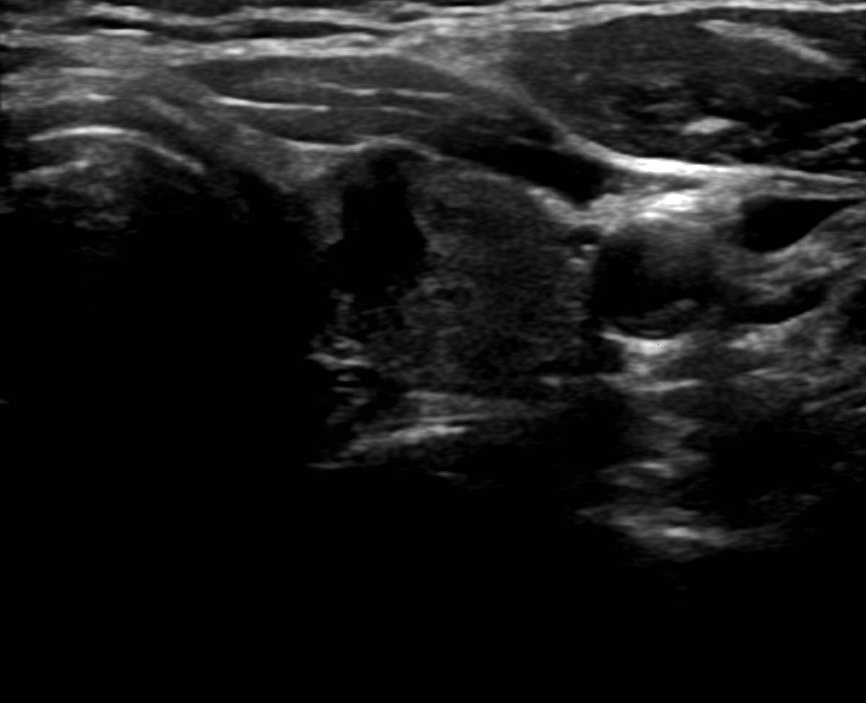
Neck ultrasound showing the thyroid, grey scale.
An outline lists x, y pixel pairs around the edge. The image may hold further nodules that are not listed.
{"nodules": [{"outline": [370, 145, 339, 176, 333, 244, 321, 269, 337, 291, 343, 326, 366, 355, 418, 363, 418, 333, 401, 299, 430, 275, 432, 246, 420, 217, 430, 176, 417, 154, 403, 144]}], "biopsy": "malignant"}